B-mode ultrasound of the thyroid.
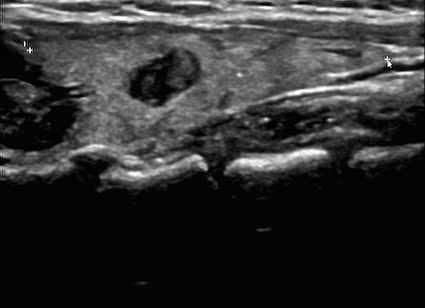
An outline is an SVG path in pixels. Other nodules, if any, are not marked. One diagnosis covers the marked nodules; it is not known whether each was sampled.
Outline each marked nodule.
Two nodules are marked, from left to right: M1 34L2 141L11 146L27 150L52 146L70 132L77 115L74 101L52 80L27 47L9 34Z; M198 57L190 49L180 45L142 62L129 78L128 91L132 99L149 107L159 108L201 80L203 66Z.
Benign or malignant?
The diagnosis recorded for this image is malignant.